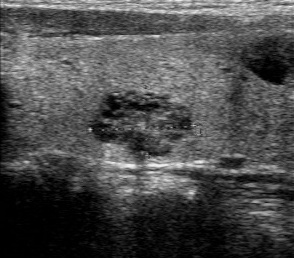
Thyroid sonogram, B-mode.
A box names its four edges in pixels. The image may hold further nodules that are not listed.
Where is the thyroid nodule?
left=86, top=82, right=197, bottom=163
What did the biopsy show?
It was benign on biopsy.